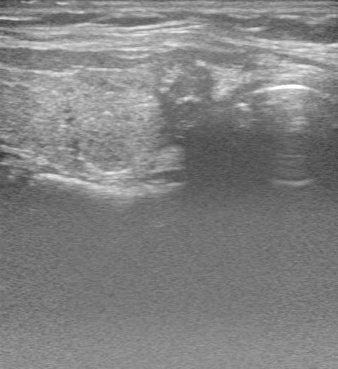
Still image from a thyroid ultrasound examination.
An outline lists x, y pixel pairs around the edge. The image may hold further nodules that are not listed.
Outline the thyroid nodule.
[169, 46, 152, 53, 145, 65, 145, 83, 148, 96, 155, 101, 157, 132, 153, 147, 183, 150, 208, 135, 214, 123, 214, 100, 219, 78, 211, 62, 203, 58, 199, 48]
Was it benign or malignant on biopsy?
Malignant.